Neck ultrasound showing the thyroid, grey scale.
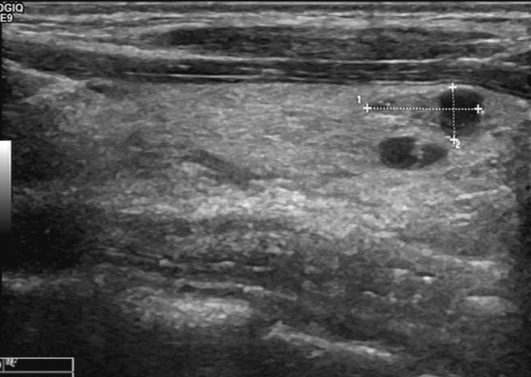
The image carries calipers.
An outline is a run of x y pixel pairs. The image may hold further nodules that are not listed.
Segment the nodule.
482 100 475 92 464 88 395 93 365 104 362 134 368 148 390 168 427 167 440 162 476 137 485 115
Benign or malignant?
Needle biopsy: benign.